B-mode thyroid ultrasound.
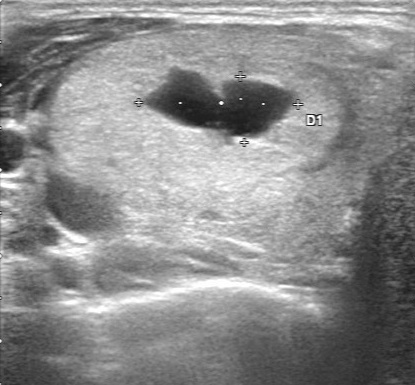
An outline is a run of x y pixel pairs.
There is a thyroid nodule at 45 123 69 166 118 206 210 214 269 196 328 166 352 128 353 100 347 75 315 40 130 33 73 75. Biopsy result: benign.